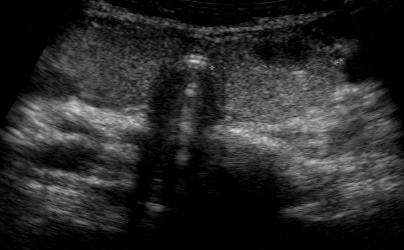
B-mode thyroid ultrasound.
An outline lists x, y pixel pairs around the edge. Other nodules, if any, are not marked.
{"nodules": [{"outline": [311, 40, 308, 35, 295, 30, 267, 32, 255, 38, 249, 50, 249, 57, 253, 63, 265, 70, 282, 73, 288, 70, 299, 69, 306, 64, 311, 56]}], "biopsy": "benign"}